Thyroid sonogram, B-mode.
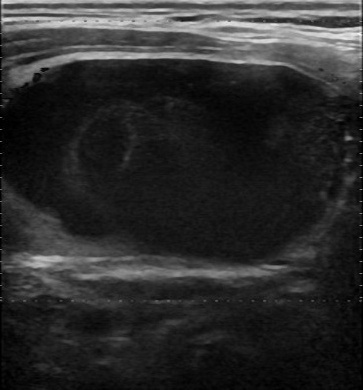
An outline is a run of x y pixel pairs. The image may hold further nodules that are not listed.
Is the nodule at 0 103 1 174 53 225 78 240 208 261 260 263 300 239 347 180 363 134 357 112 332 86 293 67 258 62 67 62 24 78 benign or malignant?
Cytology from needle biopsy was benign.